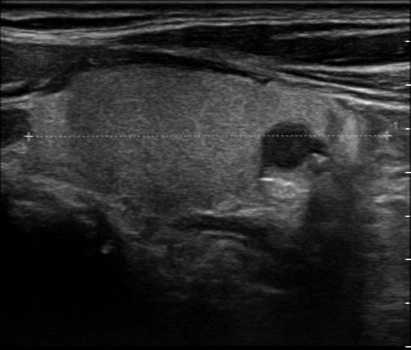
Still image from a thyroid ultrasound examination.
Calipers have been placed.
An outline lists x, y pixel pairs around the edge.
The nodule is at [330, 148, 323, 136, 315, 134, 306, 119, 300, 117, 279, 119, 271, 124, 261, 136, 259, 162, 255, 176, 264, 180, 265, 174, 270, 170, 279, 170, 291, 174, 301, 168, 316, 154, 328, 157]. It spans about a sixth of the image width. It was malignant on biopsy.